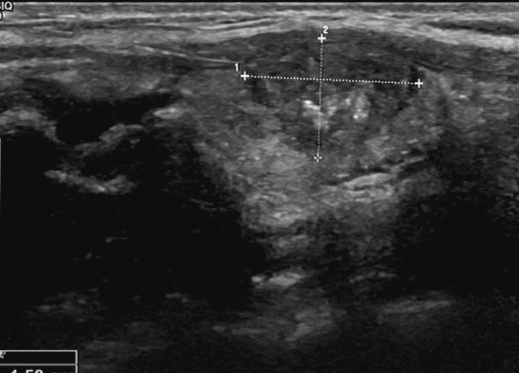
Neck ultrasound showing the thyroid, grey scale.
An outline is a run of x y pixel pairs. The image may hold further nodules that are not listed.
There is a thyroid nodule at 244 59 243 79 258 114 275 135 314 160 337 160 370 147 406 110 418 89 418 80 404 61 346 42 296 40 266 47. Biopsy result: malignant.